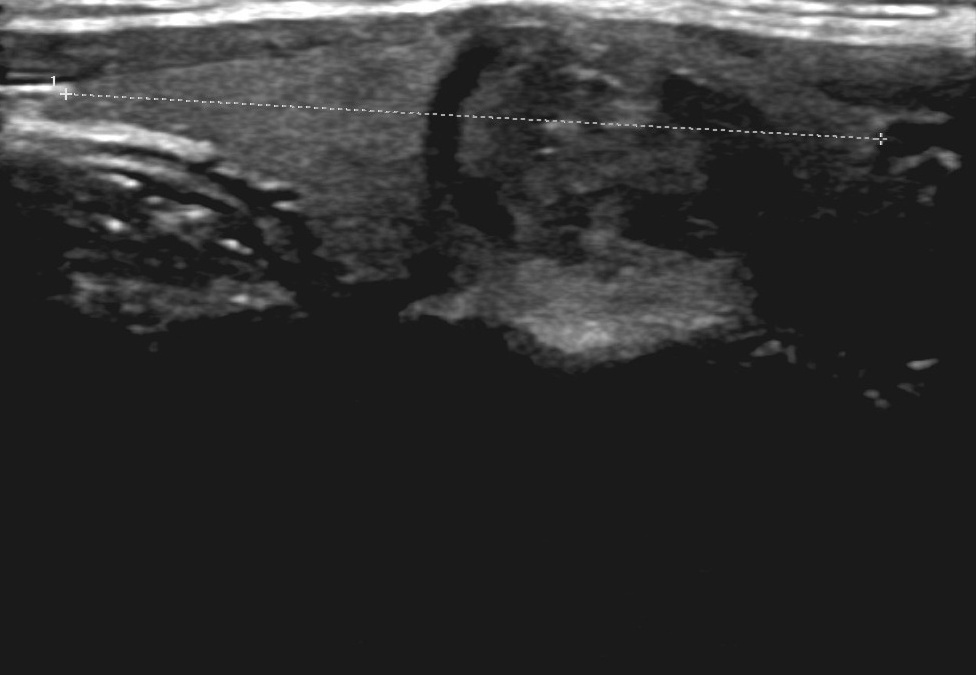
Neck ultrasound showing the thyroid, grey scale.
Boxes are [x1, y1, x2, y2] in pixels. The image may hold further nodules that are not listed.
{"nodules": [{"box": [419, 34, 791, 284]}], "biopsy": "malignant"}